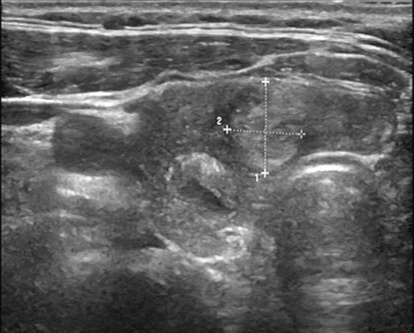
B-mode ultrasound of the thyroid.
Calipers have been placed.
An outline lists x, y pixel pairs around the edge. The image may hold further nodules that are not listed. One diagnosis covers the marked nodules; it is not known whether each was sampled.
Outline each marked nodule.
There are two marked nodules (left to right): [202, 155, 195, 157, 174, 173, 162, 201, 167, 237, 181, 255, 208, 263, 231, 250, 241, 230, 243, 201, 240, 181, 232, 166]; [256, 86, 231, 113, 223, 149, 244, 174, 271, 174, 294, 165, 305, 147, 299, 119, 288, 97, 271, 86].
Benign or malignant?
One diagnosis is recorded for this image: benign.